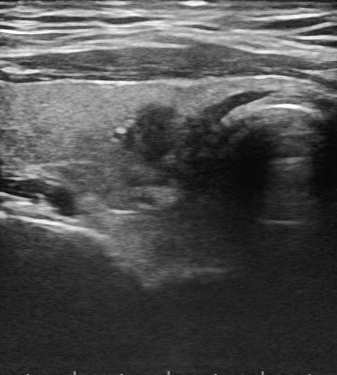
Thyroid sonogram, B-mode.
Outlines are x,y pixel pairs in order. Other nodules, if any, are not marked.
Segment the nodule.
[108,124,107,140,115,148,152,165,168,166,185,159,191,151,196,134,196,124,189,112,169,103,151,102,133,106]
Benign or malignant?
Biopsy result: benign.